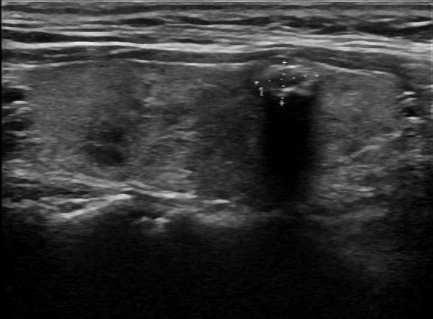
Grey-scale thyroid ultrasound image.
Calipers have been placed.
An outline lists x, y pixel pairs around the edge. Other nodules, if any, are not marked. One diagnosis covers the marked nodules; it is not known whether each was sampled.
Finding: There are two marked nodules (left to right): [90, 131, 87, 138, 87, 151, 94, 162, 99, 166, 111, 170, 119, 168, 126, 163, 129, 159, 128, 150, 125, 139, 121, 134, 106, 128, 95, 128]; [254, 77, 254, 80, 260, 92, 269, 96, 289, 100, 303, 98, 312, 90, 318, 80, 314, 66, 297, 62, 273, 62, 258, 67].
Diagnosis on record: benign, recorded for the image as a whole.